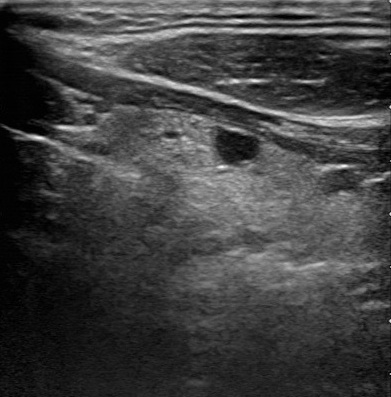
Neck ultrasound showing the thyroid, grey scale.
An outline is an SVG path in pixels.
The nodule is at M214 128L212 140L218 158L224 164L229 167H245L258 161L261 153V137L248 129L236 126H216Z. Biopsy result: benign.